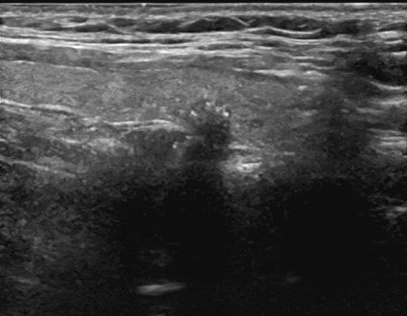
Thyroid sonogram, B-mode.
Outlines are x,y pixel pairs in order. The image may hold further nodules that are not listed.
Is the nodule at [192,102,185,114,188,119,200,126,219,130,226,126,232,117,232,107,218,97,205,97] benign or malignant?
Benign.